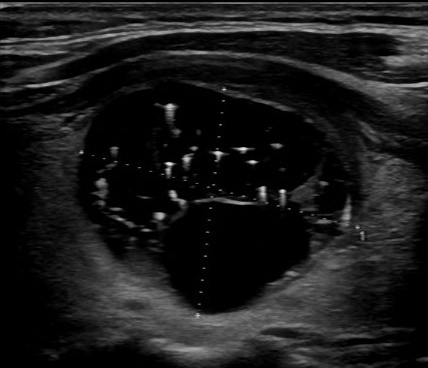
B-mode ultrasound of the thyroid.
Calipers have been placed.
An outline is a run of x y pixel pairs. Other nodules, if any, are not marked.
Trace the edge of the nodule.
97 102 81 140 73 202 133 282 182 310 223 316 268 304 358 249 369 233 367 148 355 122 322 100 269 85 156 77 117 87
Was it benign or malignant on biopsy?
Benign.